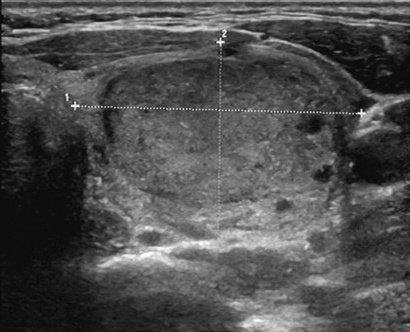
Thyroid sonogram, B-mode.
Calipers are visible.
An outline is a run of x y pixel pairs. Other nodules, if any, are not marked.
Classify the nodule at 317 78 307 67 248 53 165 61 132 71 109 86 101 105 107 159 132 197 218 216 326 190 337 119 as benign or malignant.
Needle biopsy: benign.